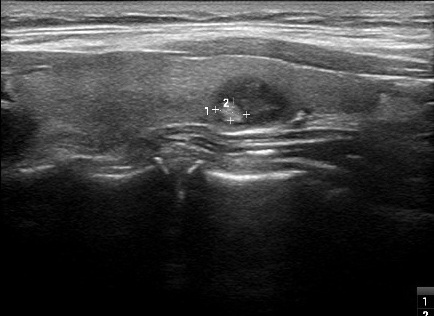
Neck ultrasound showing the thyroid, grey scale.
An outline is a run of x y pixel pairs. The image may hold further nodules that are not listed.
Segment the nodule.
211 102 211 113 220 122 232 126 250 124 267 125 286 117 294 109 294 101 287 93 265 80 253 77 227 79
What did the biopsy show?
Benign.